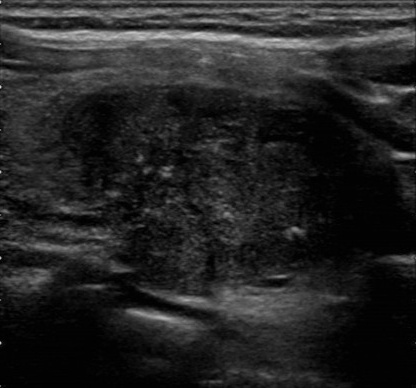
B-mode thyroid ultrasound.
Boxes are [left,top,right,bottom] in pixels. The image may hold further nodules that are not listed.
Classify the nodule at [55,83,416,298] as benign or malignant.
Malignant.